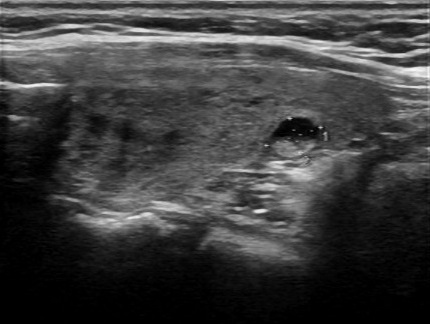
Neck ultrasound showing the thyroid, grey scale.
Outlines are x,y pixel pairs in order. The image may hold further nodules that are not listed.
Ultrasound: The nodule is at [293,115,280,120,269,131,263,141,270,152,279,159,299,162,318,155,330,134,324,124,310,117]. It spans about a sixth of the image width.
Biopsy: benign.